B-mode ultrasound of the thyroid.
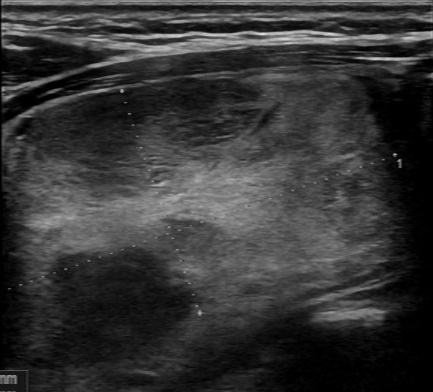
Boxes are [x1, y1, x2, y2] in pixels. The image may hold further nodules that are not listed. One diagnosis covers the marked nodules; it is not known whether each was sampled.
{"nodules": [{"box": [6, 81, 268, 203]}, {"box": [31, 250, 193, 373]}], "recorded_diagnosis": "benign"}